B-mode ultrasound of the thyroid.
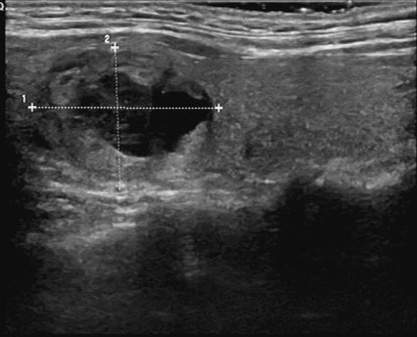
The image carries calipers.
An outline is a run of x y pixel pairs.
Biopsy-proven benign nodule at 52 53 32 100 35 114 30 140 38 148 51 150 81 172 110 183 138 183 163 176 203 177 217 163 216 104 200 82 177 74 174 56 154 49 101 46.